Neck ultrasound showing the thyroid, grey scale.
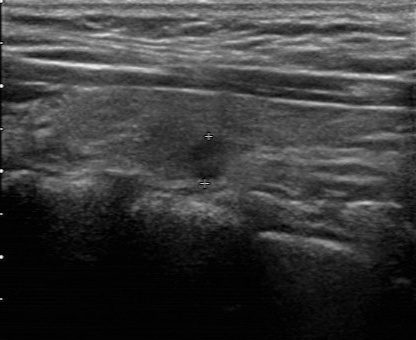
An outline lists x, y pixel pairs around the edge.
Location: [225, 136, 219, 133, 210, 133, 203, 137, 190, 141, 189, 173, 192, 180, 215, 180, 223, 175, 229, 165, 232, 152, 230, 141]
Cytology: malignant